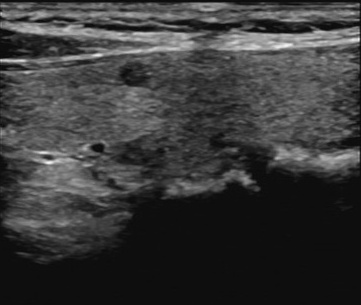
Grey-scale thyroid ultrasound image.
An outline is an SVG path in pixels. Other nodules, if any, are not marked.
Benign nodule: M121 63V79L124 84L142 85L148 80L150 72L143 61L127 60Z.